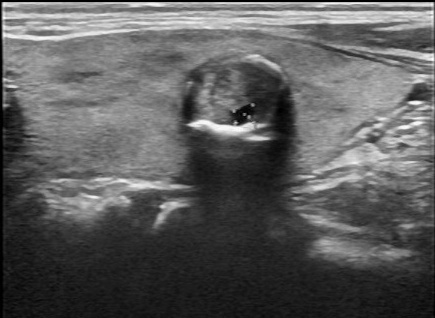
Neck ultrasound showing the thyroid, grey scale.
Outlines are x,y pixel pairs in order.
Biopsy-proven benign nodule at [291,78,272,60,253,53,215,59,188,70,179,125,192,132,228,137,249,145,290,135,294,126].